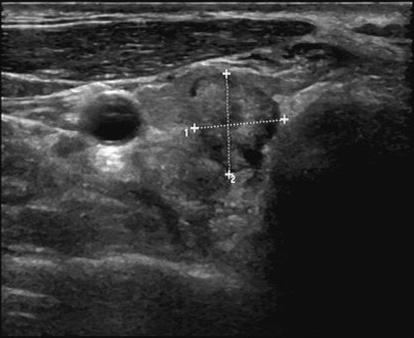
Neck ultrasound showing the thyroid, grey scale.
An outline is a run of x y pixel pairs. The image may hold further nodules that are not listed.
nodule: 197 76 189 82 186 89 184 114 189 127 200 141 204 154 221 171 239 173 259 170 265 160 263 149 281 124 279 103 263 88 234 73 214 71
biopsy: malignant